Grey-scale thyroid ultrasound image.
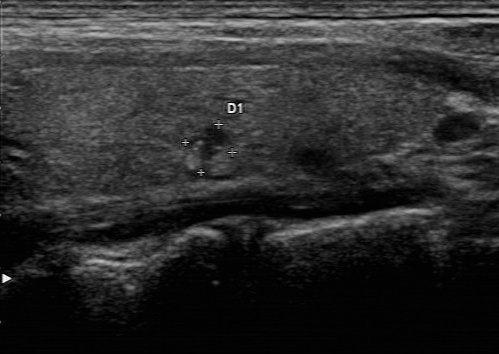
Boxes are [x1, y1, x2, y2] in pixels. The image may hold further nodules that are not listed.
{"nodules": [{"box": [179, 123, 242, 182]}], "biopsy": "malignant"}